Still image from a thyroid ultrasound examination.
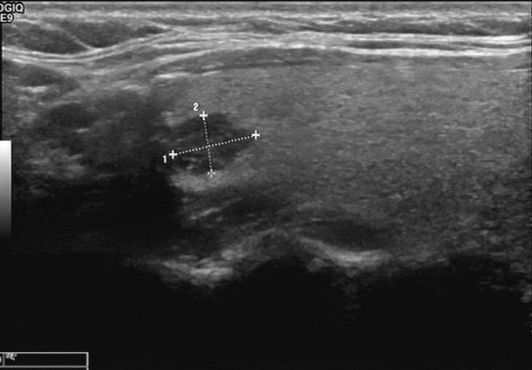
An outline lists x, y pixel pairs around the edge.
Thyroid nodule: [249, 129, 234, 117, 222, 113, 202, 113, 189, 116, 181, 120, 173, 130, 167, 145, 167, 160, 174, 170, 182, 174, 198, 175, 235, 160, 244, 153, 249, 142]. Needle biopsy: benign.